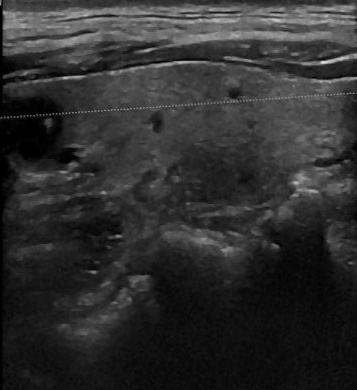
Still image from a thyroid ultrasound examination.
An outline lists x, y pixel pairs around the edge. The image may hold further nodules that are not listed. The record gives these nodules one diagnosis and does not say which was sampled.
Findings: Three nodules are marked, from left to right: [303, 191, 282, 161, 275, 141, 244, 130, 230, 143, 198, 140, 188, 144, 175, 160, 142, 171, 130, 183, 128, 194, 158, 228, 207, 238, 226, 247, 261, 238, 282, 208]; [156, 106, 149, 114, 142, 117, 142, 122, 149, 127, 150, 131, 162, 133, 166, 125, 166, 115, 162, 110]; [228, 86, 225, 93, 229, 99, 235, 102, 243, 96, 245, 90, 243, 87, 237, 85].
Recorded diagnosis: benign, recorded for the image as a whole.